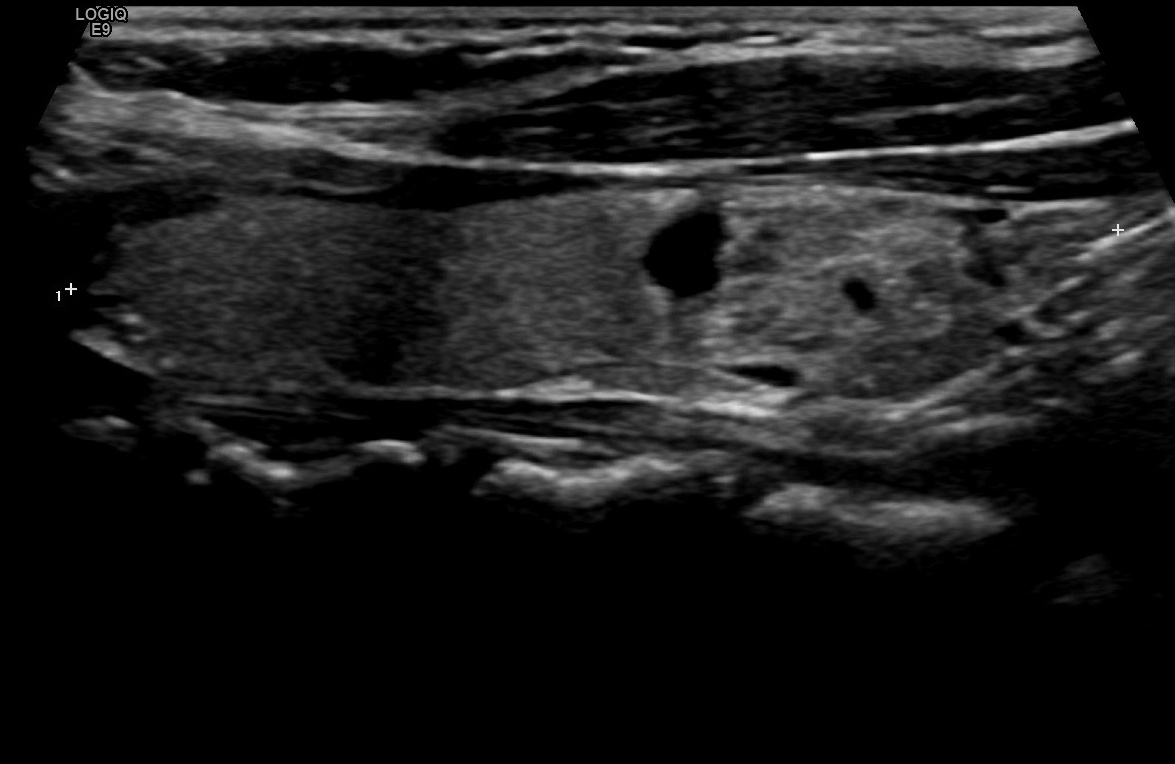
Thyroid sonogram, B-mode.
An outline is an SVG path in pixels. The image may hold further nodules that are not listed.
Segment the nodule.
M631 264L667 345L788 398H856L1000 354L1028 288V217L1016 203L951 190L761 182L673 205L639 237Z
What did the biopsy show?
Benign.